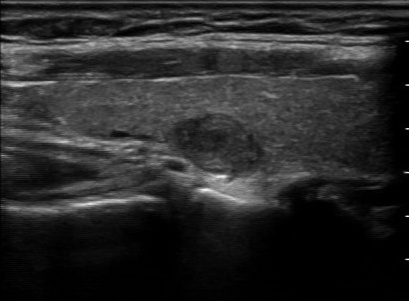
Grey-scale thyroid ultrasound image.
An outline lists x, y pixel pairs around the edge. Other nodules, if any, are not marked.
Malignant nodule (needle biopsy): [163, 125, 162, 139, 171, 158, 212, 174, 223, 182, 232, 182, 254, 172, 263, 165, 265, 153, 253, 128, 238, 114, 205, 107, 182, 114].